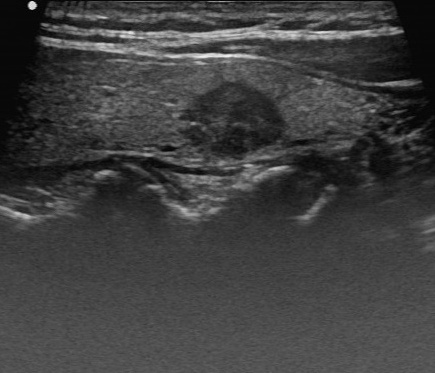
Grey-scale thyroid ultrasound image.
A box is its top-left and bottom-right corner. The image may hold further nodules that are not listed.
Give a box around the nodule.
(176, 82), (290, 165)
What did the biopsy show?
Malignant.